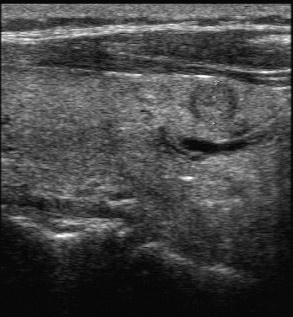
B-mode ultrasound of the thyroid.
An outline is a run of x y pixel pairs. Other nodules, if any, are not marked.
Benign nodule (needle biopsy): 161 106 169 133 177 137 235 142 249 138 265 128 276 110 276 102 269 93 259 88 243 88 222 82 180 78 171 83.